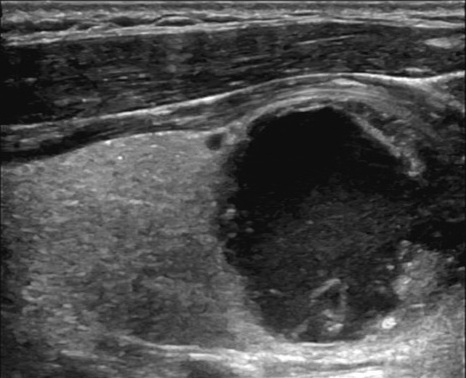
Neck ultrasound showing the thyroid, grey scale.
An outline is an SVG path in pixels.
Ultrasound: The nodule is at M393 104L345 93L285 99L249 121L219 170L214 224L221 256L256 326L290 347L345 350L376 343L423 313L456 273L462 225L454 177L415 117Z.
Biopsy: benign.